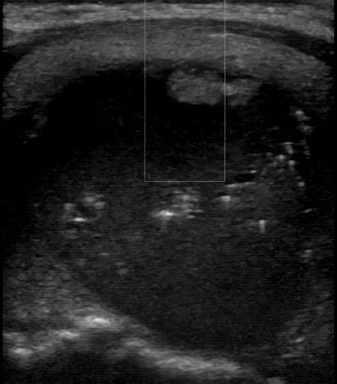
Still image from a thyroid ultrasound examination.
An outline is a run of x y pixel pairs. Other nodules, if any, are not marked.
Benign nodule (needle biopsy): 53 87 14 154 15 206 55 267 135 333 187 356 314 374 337 356 336 110 295 77 153 51 101 57.